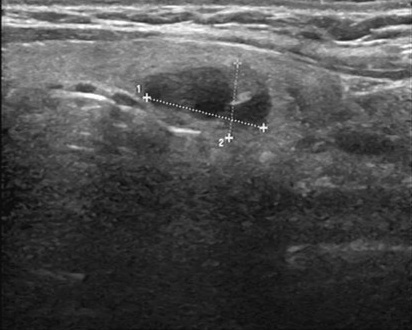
B-mode thyroid ultrasound.
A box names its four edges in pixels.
Location: left=136, top=59, right=267, bottom=135
Cytology: benign